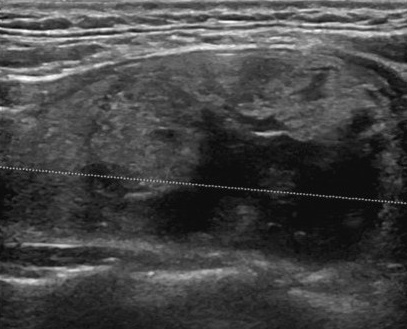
Grey-scale thyroid ultrasound image.
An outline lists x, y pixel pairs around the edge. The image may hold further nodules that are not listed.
{"nodules": [{"outline": [407, 80, 388, 64, 318, 44, 146, 58, 121, 68, 91, 99, 78, 178, 95, 207, 168, 243, 284, 258, 309, 271, 374, 261, 407, 220]}], "biopsy": "benign"}